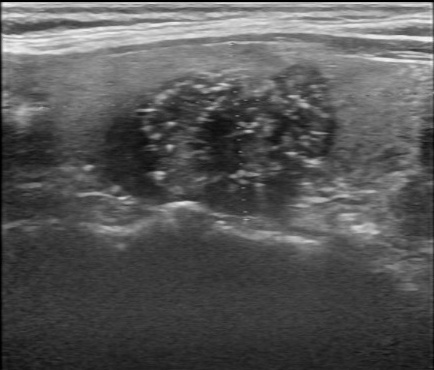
B-mode thyroid ultrasound.
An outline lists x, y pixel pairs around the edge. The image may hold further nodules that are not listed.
{"nodules": [{"outline": [331, 83, 311, 65, 257, 64, 173, 76, 111, 112, 97, 145, 97, 175, 123, 192, 215, 223, 253, 225, 281, 218, 309, 201, 334, 173, 342, 134]}], "biopsy": "malignant"}